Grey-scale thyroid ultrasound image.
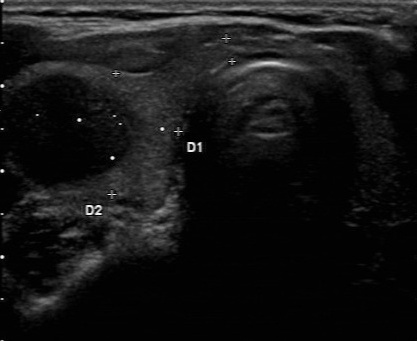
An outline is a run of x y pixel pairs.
A nodule is marked at 15 92 7 112 6 146 14 167 26 178 43 184 75 187 110 178 129 162 136 130 130 106 115 86 90 75 55 73 28 81. Biopsy result: benign.